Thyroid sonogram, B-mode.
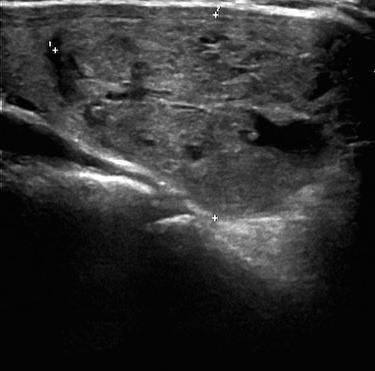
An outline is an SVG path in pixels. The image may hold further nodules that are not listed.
Thyroid nodule: M48 42L51 89L71 129L215 217L267 216L299 203L335 171L365 128L369 96L362 71L343 50L319 39L215 26L88 23L58 29Z. Cytology from needle biopsy was benign.